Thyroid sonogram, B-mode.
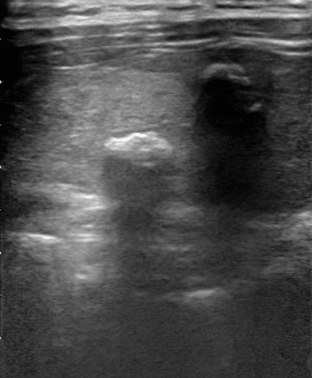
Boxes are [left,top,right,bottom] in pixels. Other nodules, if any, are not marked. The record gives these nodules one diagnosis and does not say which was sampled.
Location 1: [102,128,178,167]
Location 2: [194,62,265,114]
Diagnosis: benign (for the image as a whole)